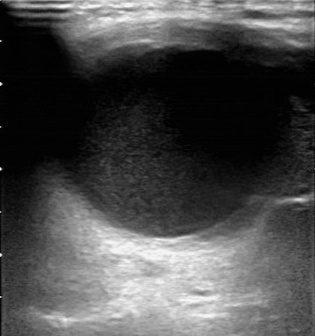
Neck ultrasound showing the thyroid, grey scale.
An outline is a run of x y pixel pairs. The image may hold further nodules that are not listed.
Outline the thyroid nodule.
125 44 85 73 64 97 57 120 57 162 69 191 109 226 145 240 198 238 229 223 262 197 290 159 294 97 284 70 259 55 227 47
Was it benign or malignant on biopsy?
Needle biopsy: benign.